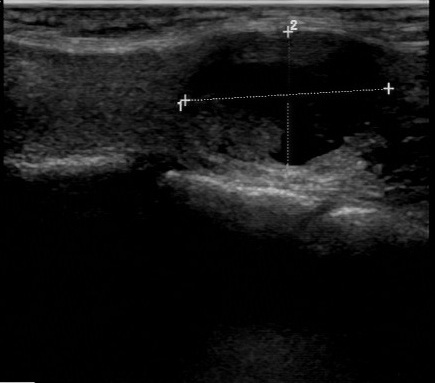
Neck ultrasound showing the thyroid, grey scale.
Calipers are visible.
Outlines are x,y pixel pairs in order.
Ultrasound: Thyroid nodule: [397,59,373,41,327,28,291,26,226,36,207,43,179,70,177,113,183,134,195,149,232,170,301,169,355,157,385,141,397,121,402,92]. It spans about half of the image width.
Biopsy: benign.